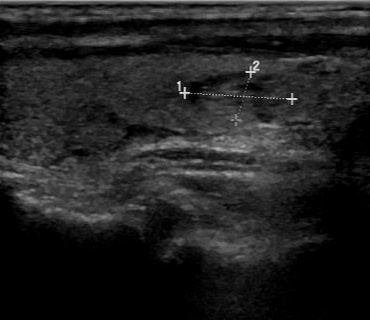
Neck ultrasound showing the thyroid, grey scale.
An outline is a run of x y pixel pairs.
nodule: 180 85 180 93 195 114 216 128 254 128 270 124 292 111 302 97 302 85 294 76 257 66 232 66 194 74 185 78
biopsy: benign